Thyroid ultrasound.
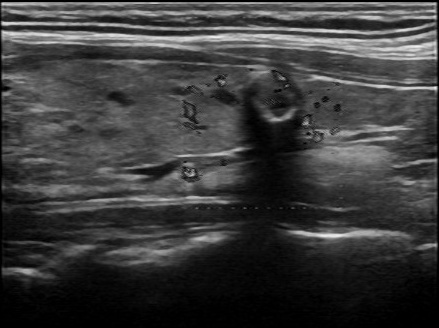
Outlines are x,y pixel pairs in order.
The nodule is at [252,79,250,88,250,107,257,117,274,124,287,121,297,114,297,100,294,89,283,78,268,72]. Cytology from needle biopsy was benign.